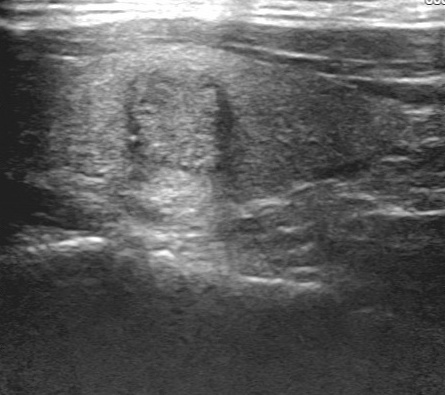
Still image from a thyroid ultrasound examination.
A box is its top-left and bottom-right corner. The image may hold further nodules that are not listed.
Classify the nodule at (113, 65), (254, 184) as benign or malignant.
Malignant.